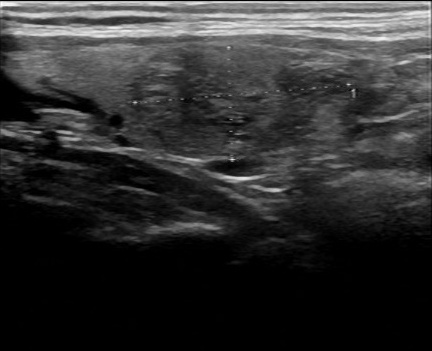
Neck ultrasound showing the thyroid, grey scale.
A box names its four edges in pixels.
A focal thyroid nodule is seen at left=130, top=37, right=359, bottom=159. It was benign on biopsy.